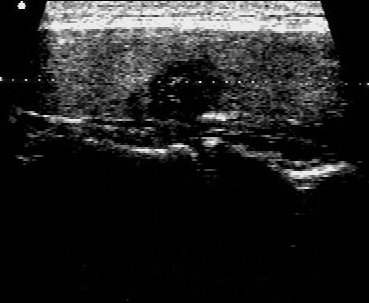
B-mode thyroid ultrasound.
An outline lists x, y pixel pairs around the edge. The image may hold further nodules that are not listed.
nodule: [224, 72, 215, 64, 204, 60, 169, 62, 155, 69, 129, 93, 122, 111, 125, 117, 132, 120, 160, 124, 195, 123, 213, 119, 224, 96, 226, 83]
biopsy: malignant